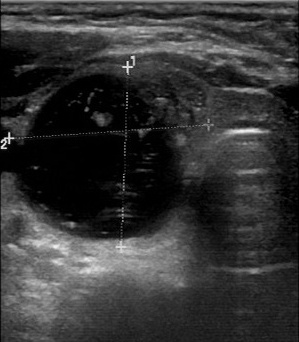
Thyroid sonogram, B-mode.
Calipers have been placed.
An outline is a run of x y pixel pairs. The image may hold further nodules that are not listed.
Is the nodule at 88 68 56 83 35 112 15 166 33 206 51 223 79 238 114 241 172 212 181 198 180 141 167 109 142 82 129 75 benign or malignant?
It was benign on biopsy.